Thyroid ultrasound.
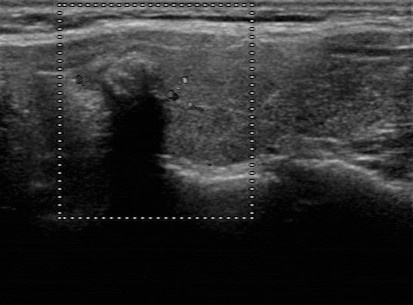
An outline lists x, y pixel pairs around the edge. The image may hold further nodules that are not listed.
{"nodules": [{"outline": [104, 73, 103, 80, 113, 92, 122, 96, 129, 97, 154, 94, 164, 86, 165, 81, 164, 66, 154, 58, 140, 55, 123, 56, 116, 58, 108, 66]}], "biopsy": "malignant"}